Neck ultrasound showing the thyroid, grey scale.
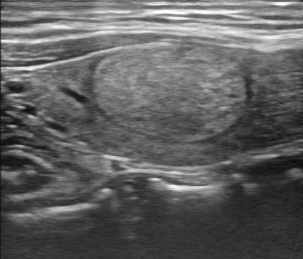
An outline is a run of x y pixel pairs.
Ultrasound: There is a thyroid nodule at 77 87 87 109 104 128 159 146 200 147 222 142 239 132 263 109 269 91 265 62 234 49 195 42 99 50 82 59.
Biopsy: benign.